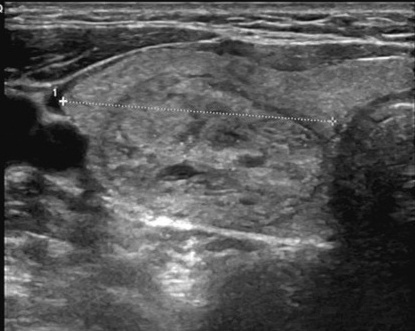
Thyroid sonogram, B-mode.
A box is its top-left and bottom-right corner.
There is a thyroid nodule at (100, 73), (327, 231). Needle biopsy: benign.